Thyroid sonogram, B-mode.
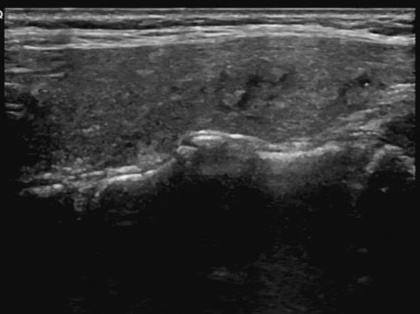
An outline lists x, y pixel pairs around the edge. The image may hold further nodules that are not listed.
{"nodules": [{"outline": [281, 63, 270, 60, 252, 59, 235, 62, 222, 69, 218, 92, 220, 109, 234, 116, 259, 117, 275, 111, 288, 93, 292, 79]}], "biopsy": "benign"}